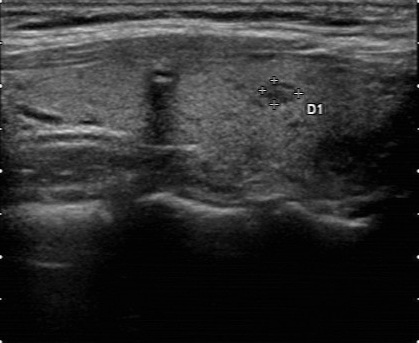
Thyroid sonogram, B-mode.
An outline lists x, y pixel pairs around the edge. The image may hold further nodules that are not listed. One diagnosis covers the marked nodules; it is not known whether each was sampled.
{"nodules": [{"outline": [146, 71, 146, 81, 156, 87, 170, 89, 182, 83, 178, 72, 169, 67, 157, 66]}, {"outline": [260, 89, 263, 99, 271, 103, 288, 104, 298, 99, 300, 92, 299, 86, 289, 80, 283, 79, 268, 80, 263, 83]}], "recorded_diagnosis": "malignant"}